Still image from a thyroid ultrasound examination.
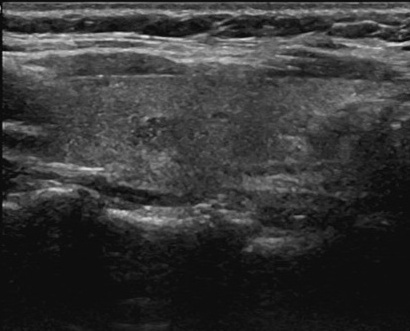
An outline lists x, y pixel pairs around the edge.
nodule: [136, 119, 128, 131, 135, 147, 151, 155, 165, 156, 181, 145, 180, 129, 171, 116, 152, 116]
biopsy: malignant